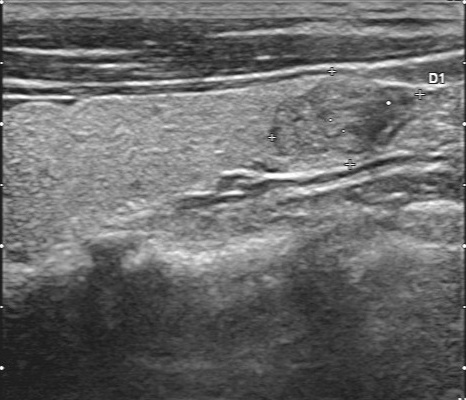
B-mode thyroid ultrasound.
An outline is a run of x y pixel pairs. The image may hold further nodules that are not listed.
A focal thyroid nodule is seen at 420 98 409 88 384 85 370 77 344 71 322 75 313 86 277 102 269 128 273 152 288 157 291 166 301 171 351 168 394 150 411 122 419 120. Cytology from needle biopsy was malignant.